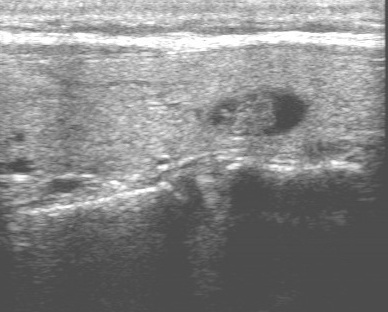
B-mode ultrasound of the thyroid.
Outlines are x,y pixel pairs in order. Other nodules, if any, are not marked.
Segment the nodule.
[303,107,289,92,265,86,248,87,224,95,212,107,210,121,217,131,222,134,241,138,270,138,289,133,305,120]
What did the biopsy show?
Benign.